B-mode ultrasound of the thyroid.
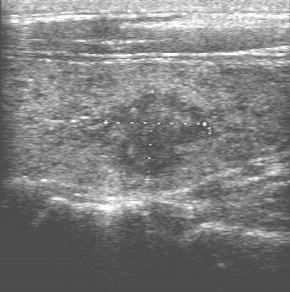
The image carries calipers.
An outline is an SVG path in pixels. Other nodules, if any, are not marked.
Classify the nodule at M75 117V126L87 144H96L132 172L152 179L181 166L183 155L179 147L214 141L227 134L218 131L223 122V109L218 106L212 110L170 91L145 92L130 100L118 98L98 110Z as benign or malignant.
Malignant.